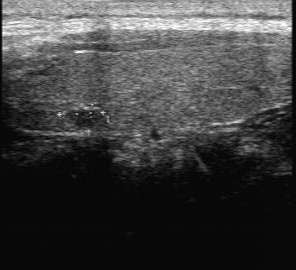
Still image from a thyroid ultrasound examination.
The image carries calipers.
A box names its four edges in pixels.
A focal thyroid nodule is seen at left=67, top=103, right=109, bottom=133. Cytology from needle biopsy was benign.